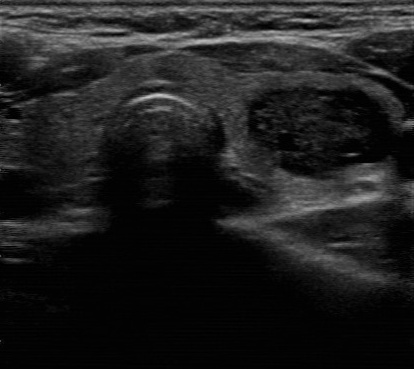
Thyroid sonogram, B-mode.
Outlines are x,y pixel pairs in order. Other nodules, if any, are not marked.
A focal thyroid nodule is seen at [394,153,396,125,386,100,348,82,329,87,276,84,251,88,242,96,244,126,271,163,300,176,336,177,347,168,383,162]. It was malignant on biopsy.